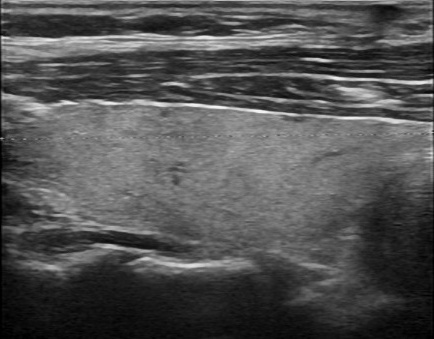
Still image from a thyroid ultrasound examination.
Calipers have been placed.
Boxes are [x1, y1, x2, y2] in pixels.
nodule: [142, 109, 227, 172]
biopsy: benign